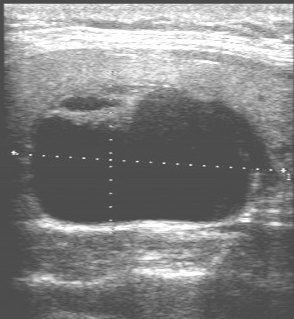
B-mode ultrasound of the thyroid.
Calipers have been placed.
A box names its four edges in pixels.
Finding: A nodule is marked at left=25, top=73, right=278, bottom=225.
Biopsy outcome: benign.